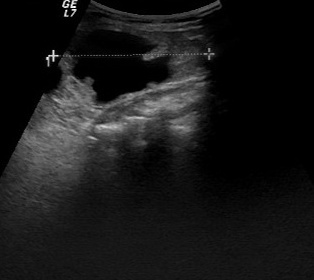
Still image from a thyroid ultrasound examination.
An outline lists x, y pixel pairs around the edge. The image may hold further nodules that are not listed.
{"nodules": [{"outline": [63, 38, 67, 75, 86, 101, 95, 105, 107, 105, 182, 84, 201, 74, 209, 63, 207, 51, 185, 35, 82, 25, 69, 29]}], "biopsy": "benign"}